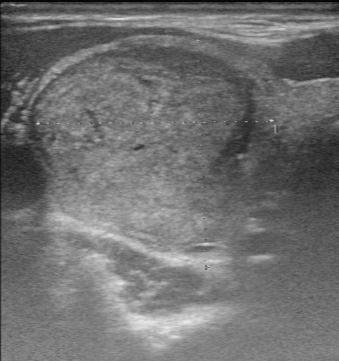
B-mode thyroid ultrasound.
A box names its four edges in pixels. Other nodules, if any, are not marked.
A thyroid nodule, benign on biopsy, at left=35, top=58, right=243, bottom=268.